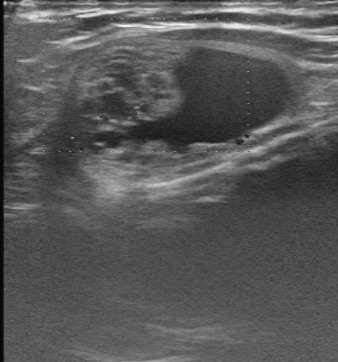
Grey-scale thyroid ultrasound image.
The image carries calipers.
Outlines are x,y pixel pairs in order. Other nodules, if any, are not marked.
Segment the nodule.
[63,91,67,147,80,162,114,173,162,173,215,160,268,137,294,108,287,67,276,60,226,46,114,40,99,47,69,72]
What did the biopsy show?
Benign.